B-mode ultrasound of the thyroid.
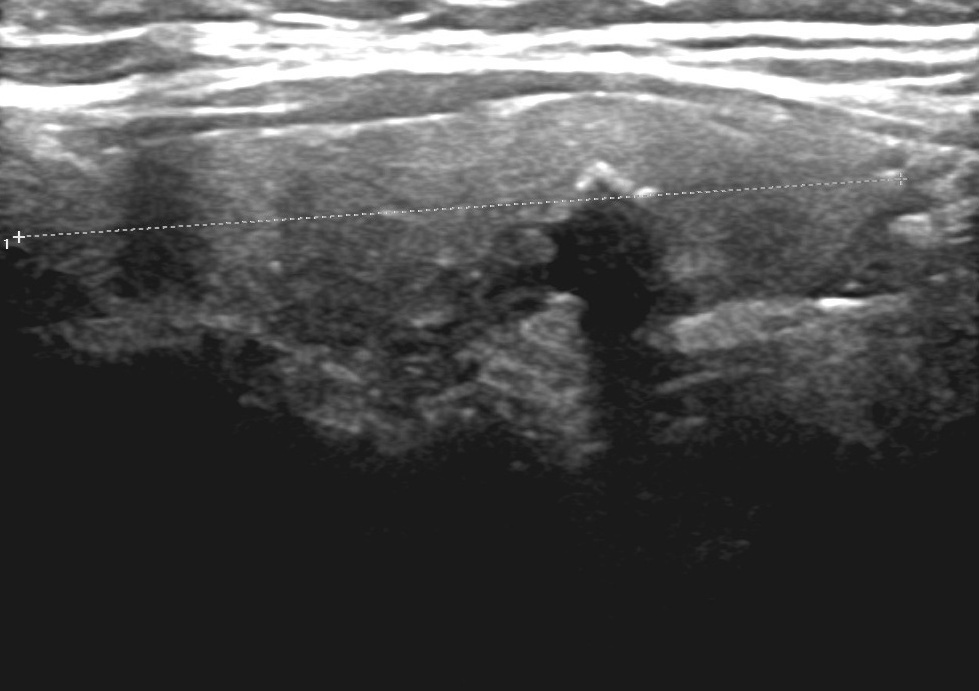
The image carries calipers.
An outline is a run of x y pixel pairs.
A nodule is marked at 665 185 641 170 601 159 577 165 553 181 534 203 515 233 514 253 528 270 548 274 599 272 628 255 662 223 672 203. Malignant on needle biopsy.